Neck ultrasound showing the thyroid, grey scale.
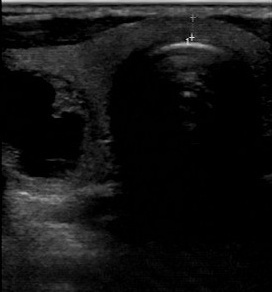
The image carries calipers.
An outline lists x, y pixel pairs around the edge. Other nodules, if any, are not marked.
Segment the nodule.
[4, 70, 0, 164, 31, 179, 65, 179, 76, 167, 84, 140, 83, 95, 68, 78, 44, 68]
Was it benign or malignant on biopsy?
It was benign on biopsy.